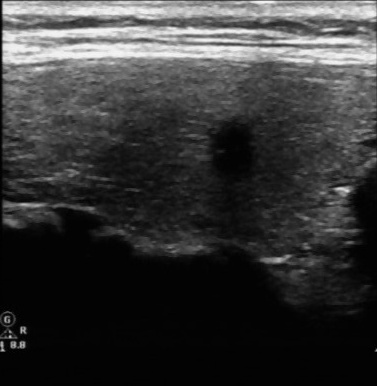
Still image from a thyroid ultrasound examination.
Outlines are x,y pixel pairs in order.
Ultrasound: The nodule is at [260,114,241,116,218,122,212,125,206,132,208,157,215,178,248,181,257,176,254,135,262,130,263,122].
Biopsy: malignant.